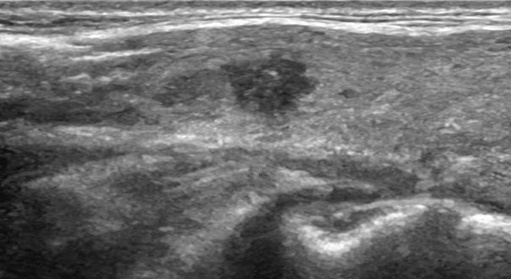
Neck ultrasound showing the thyroid, grey scale.
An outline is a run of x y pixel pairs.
nodule: 311 70 282 54 263 63 231 63 225 71 230 80 230 92 235 102 247 110 253 111 280 108 291 103 296 98 312 92 313 81 302 73
biopsy: malignant